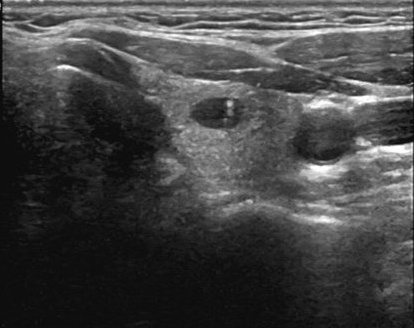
B-mode thyroid ultrasound.
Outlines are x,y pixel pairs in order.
A nodule is marked at [190,105,188,116,202,129,216,131,233,131,241,122,245,108,242,100,226,95,207,96,196,99]. It was malignant on biopsy.